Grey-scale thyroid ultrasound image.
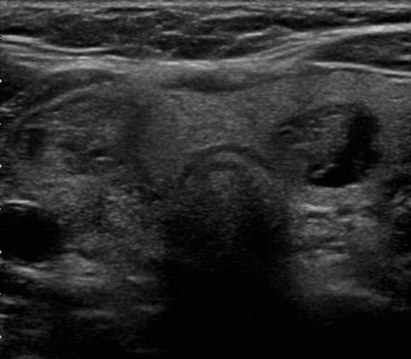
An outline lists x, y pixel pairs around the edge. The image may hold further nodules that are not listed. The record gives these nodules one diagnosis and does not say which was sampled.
{"nodules": [{"outline": [141, 121, 137, 112, 122, 101, 105, 97, 79, 99, 54, 112, 40, 114, 22, 123, 12, 142, 13, 152, 19, 160, 61, 175, 98, 177, 118, 169, 141, 147]}, {"outline": [98, 195, 96, 202, 98, 226, 104, 233, 114, 237, 132, 239, 148, 235, 164, 222, 168, 212, 166, 200, 163, 195, 153, 189, 143, 187, 136, 183, 112, 183, 105, 186]}, {"outline": [381, 113, 365, 102, 345, 101, 309, 113, 275, 118, 268, 132, 270, 156, 281, 170, 300, 183, 337, 189, 360, 185, 372, 178, 380, 165, 383, 150]}], "recorded_diagnosis": "benign"}